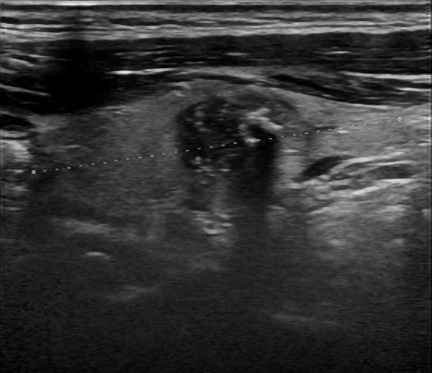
Still image from a thyroid ultrasound examination.
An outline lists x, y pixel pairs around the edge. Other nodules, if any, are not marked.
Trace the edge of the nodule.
[174, 128, 177, 158, 183, 166, 203, 174, 256, 176, 272, 173, 301, 158, 310, 143, 305, 121, 288, 103, 260, 96, 225, 95, 199, 99, 180, 109]
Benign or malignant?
It was malignant on biopsy.